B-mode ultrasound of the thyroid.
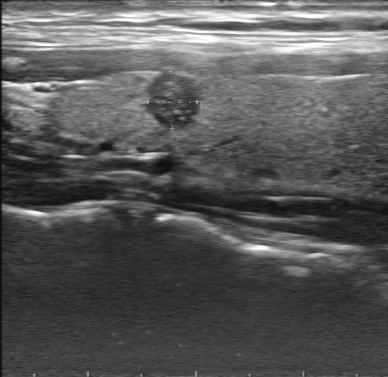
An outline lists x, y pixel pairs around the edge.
A nodule is marked at [164, 69, 151, 76, 146, 82, 141, 99, 141, 110, 163, 129, 171, 132, 184, 131, 195, 124, 198, 119, 203, 99, 202, 84, 193, 77]. Its width is about a sixth of the image's. Needle biopsy: malignant.